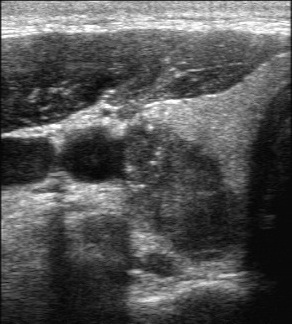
Still image from a thyroid ultrasound examination.
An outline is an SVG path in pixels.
nodule: M135 115L122 129L127 219L140 231L158 239L182 262L224 264L247 244L250 195L225 183L222 161L185 140L156 117Z
biopsy: malignant